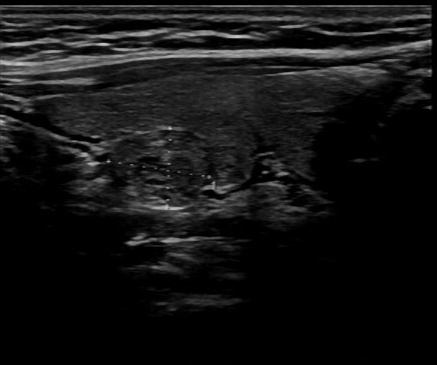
Still image from a thyroid ultrasound examination.
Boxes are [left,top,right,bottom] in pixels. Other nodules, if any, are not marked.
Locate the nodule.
[92,117,257,211]
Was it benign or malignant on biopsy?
Biopsy result: benign.